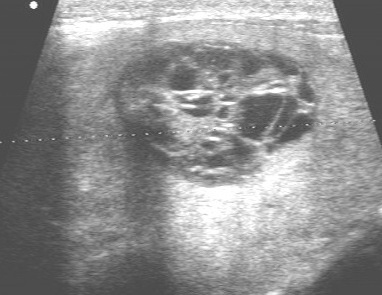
Grey-scale thyroid ultrasound image.
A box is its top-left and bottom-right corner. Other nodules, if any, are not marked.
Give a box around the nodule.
(116, 42), (320, 176)
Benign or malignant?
Benign.